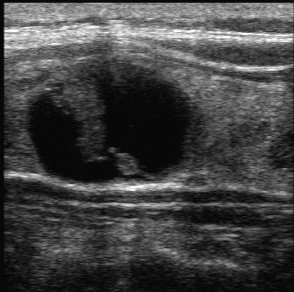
Grey-scale thyroid ultrasound image.
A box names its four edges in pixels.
A focal thyroid nodule is seen at left=25, top=66, right=198, bottom=184. Cytology from needle biopsy was benign.